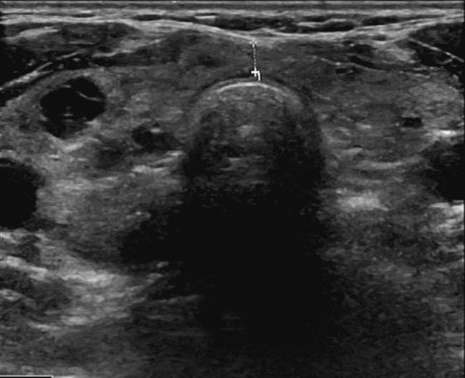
B-mode ultrasound of the thyroid.
The image carries calipers.
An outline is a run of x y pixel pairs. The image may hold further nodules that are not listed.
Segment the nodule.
95 80 86 76 64 79 49 85 40 101 38 110 40 123 48 133 57 139 70 140 81 137 92 129 103 114 107 101
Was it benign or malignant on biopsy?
Benign.